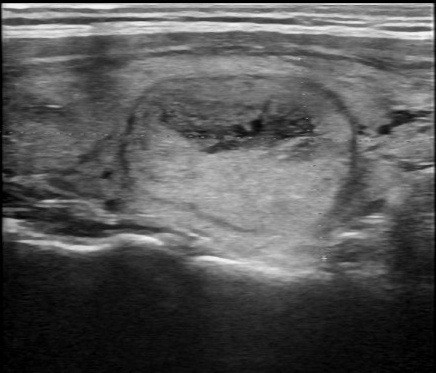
B-mode ultrasound of the thyroid.
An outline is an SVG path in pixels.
Findings: A focal thyroid nodule is seen at M127 108L115 166L121 182L148 200L173 204L210 224L285 241L314 238L382 212L385 201L367 200L372 167L360 157V122L339 95L309 77L251 71L169 74L145 85Z.
Cytology: benign.